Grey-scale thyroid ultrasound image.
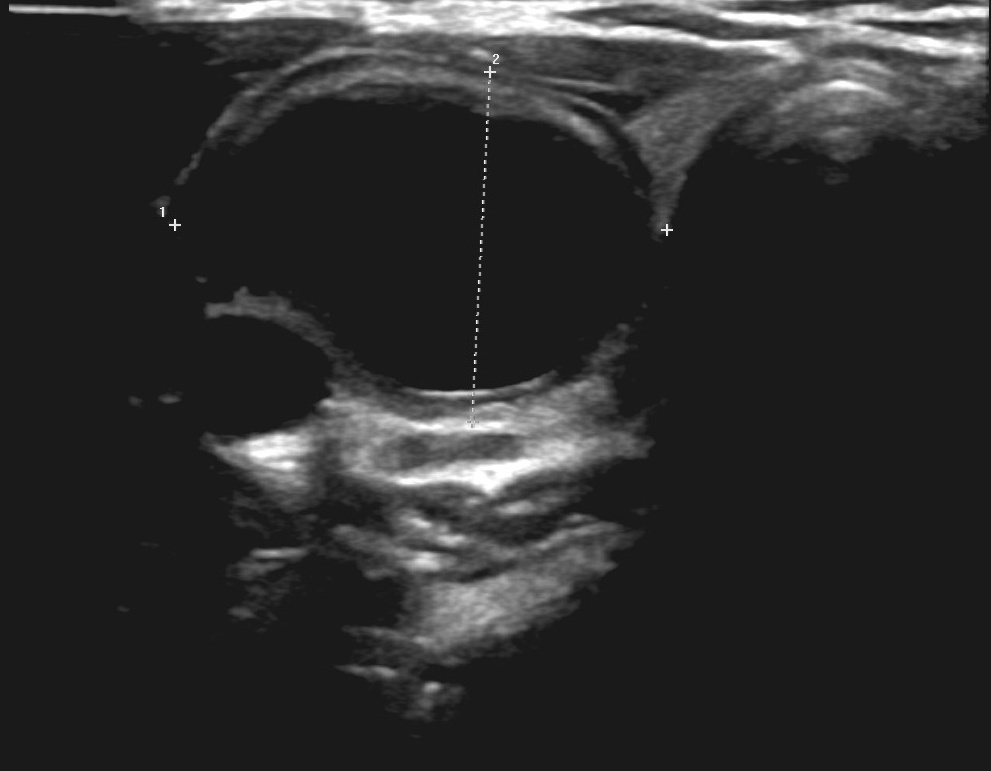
Calipers have been placed.
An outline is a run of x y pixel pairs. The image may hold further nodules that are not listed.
nodule: 175 196 167 238 180 272 211 300 314 327 357 383 441 410 512 398 578 367 626 310 650 235 650 202 606 128 496 68 409 56 294 75 221 137
biopsy: benign